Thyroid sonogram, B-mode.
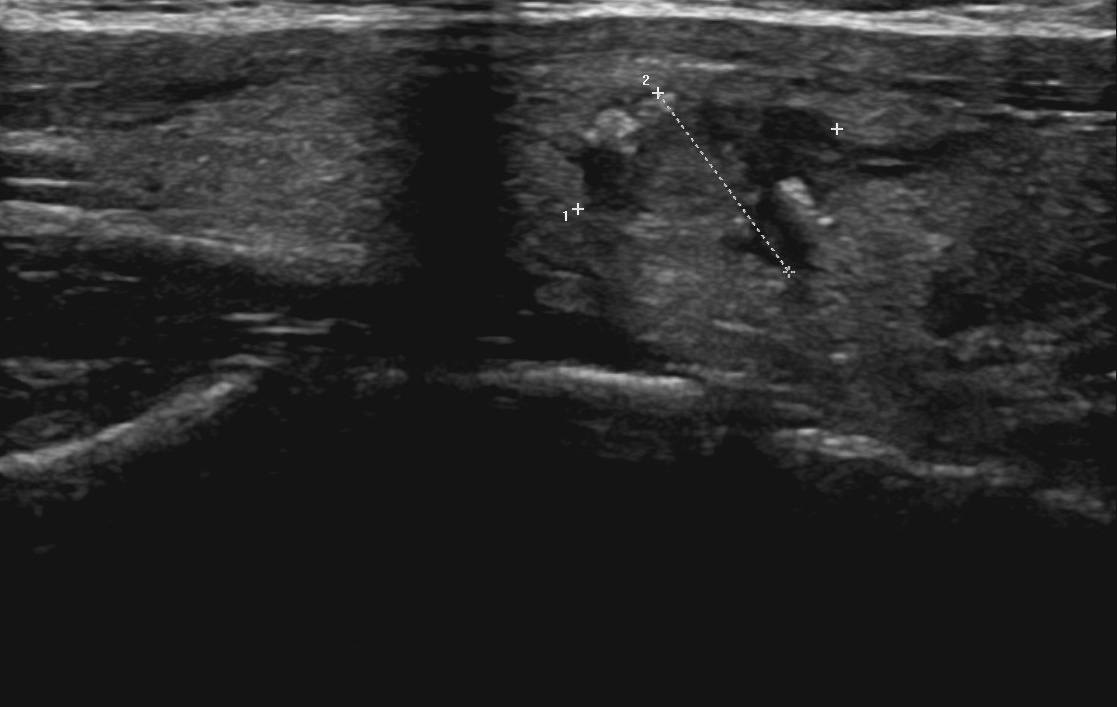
Calipers have been placed.
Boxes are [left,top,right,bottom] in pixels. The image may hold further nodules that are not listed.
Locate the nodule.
[581,85,847,279]
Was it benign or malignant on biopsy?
Malignant on needle biopsy.